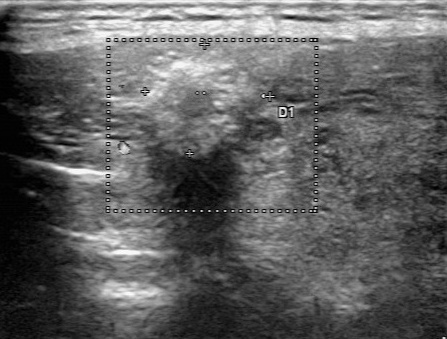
Still image from a thyroid ultrasound examination.
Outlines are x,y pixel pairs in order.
A nodule is marked at [197,35,146,51,135,76,75,100,66,122,121,153,129,186,145,210,202,225,232,217,254,182,291,164,301,155,303,133,301,122,252,66,221,43]. Biopsy result: malignant.